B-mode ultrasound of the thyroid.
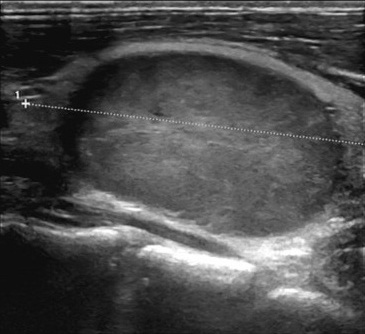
Calipers have been placed.
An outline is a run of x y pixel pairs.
Findings: A focal thyroid nodule is seen at 48 128 53 153 81 191 229 242 282 238 365 216 365 156 337 105 301 80 239 56 196 48 118 53 71 85.
Cytology: malignant.